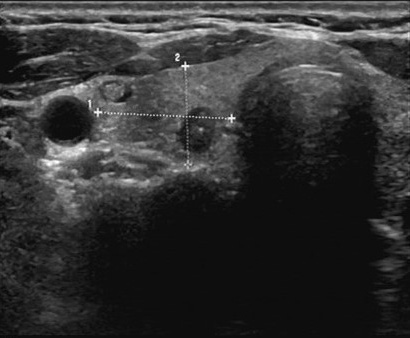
Thyroid sonogram, B-mode.
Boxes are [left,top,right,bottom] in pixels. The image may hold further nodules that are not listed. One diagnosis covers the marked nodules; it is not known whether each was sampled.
Finding: Two nodules are marked, from left to right: [97,80,129,102]; [176,105,217,154].
Diagnosis on record: malignant, recorded for the image as a whole.